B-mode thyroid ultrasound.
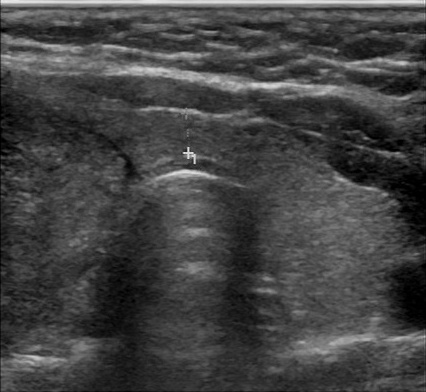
The image carries calipers.
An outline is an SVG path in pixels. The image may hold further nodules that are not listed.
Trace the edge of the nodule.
M2 70L0 292L47 290L70 282L122 238L130 225L138 170L123 145L96 122L28 95Z
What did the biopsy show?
Malignant.